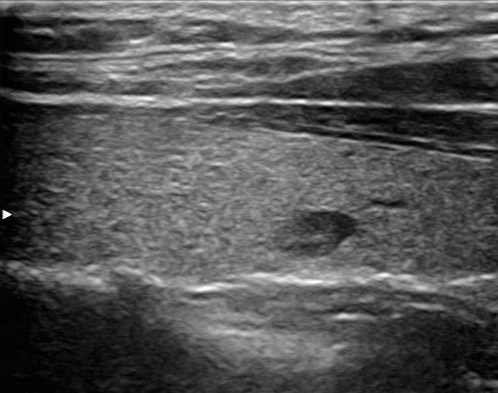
B-mode thyroid ultrasound.
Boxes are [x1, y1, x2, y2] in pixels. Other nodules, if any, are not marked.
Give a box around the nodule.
[277, 207, 365, 256]
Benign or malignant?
It was benign on biopsy.